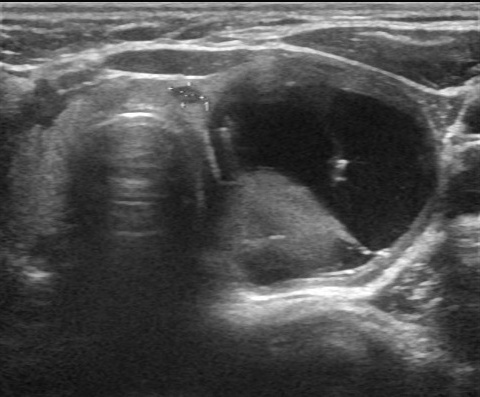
B-mode ultrasound of the thyroid.
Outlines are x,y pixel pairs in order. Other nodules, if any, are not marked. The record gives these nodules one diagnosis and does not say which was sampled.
Nodule 1: [168,88,171,96,179,103,190,105,206,103,206,99,202,90,194,84,178,84]
Nodule 2: [231,84,212,107,204,132,218,179,238,182,273,170,378,255,440,197,441,144,406,89,353,69,307,60,278,64]
Recorded diagnosis: benign (for the image as a whole)